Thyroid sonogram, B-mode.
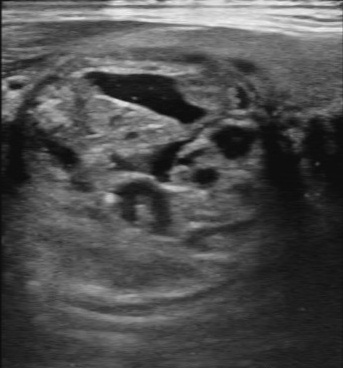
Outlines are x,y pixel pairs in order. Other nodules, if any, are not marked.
Thyroid nodule: [33,91,12,151,12,185,23,212,97,241,201,265,254,270,278,251,289,212,279,133,261,90,243,72,206,58,83,53,54,67]. Benign on needle biopsy.